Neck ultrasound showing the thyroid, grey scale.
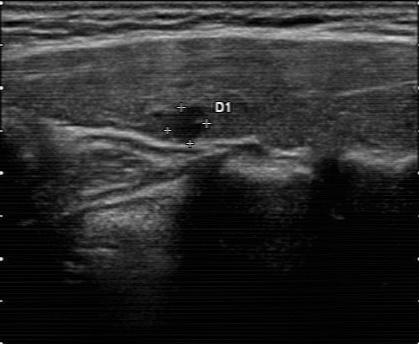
Calipers have been placed.
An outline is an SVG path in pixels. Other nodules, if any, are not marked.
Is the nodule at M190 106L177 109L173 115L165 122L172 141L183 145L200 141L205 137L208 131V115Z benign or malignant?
Malignant.